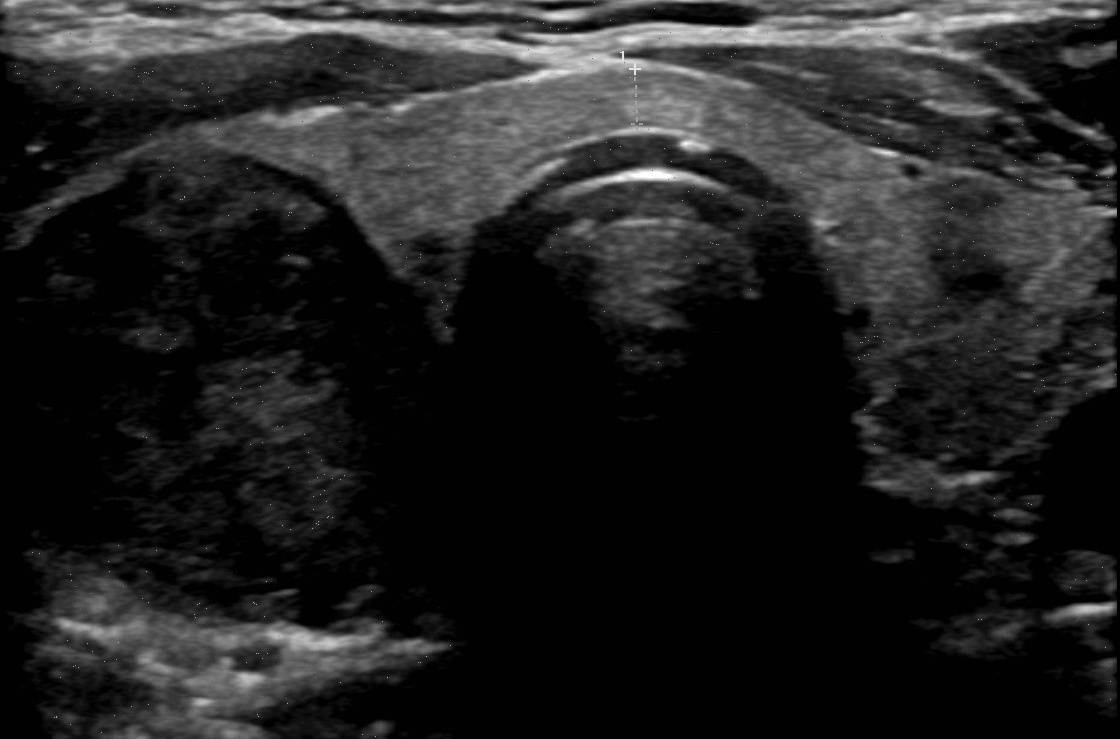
B-mode thyroid ultrasound.
Calipers are visible.
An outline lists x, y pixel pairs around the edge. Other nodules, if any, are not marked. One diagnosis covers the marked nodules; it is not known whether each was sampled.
Findings: Two nodules are marked, from left to right: [7, 243, 0, 478, 64, 544, 141, 596, 230, 625, 288, 614, 329, 630, 381, 619, 457, 633, 448, 343, 339, 187, 227, 141, 128, 157]; [907, 154, 885, 210, 934, 252, 919, 288, 970, 320, 1039, 279, 1017, 265, 1011, 194].
Recorded diagnosis: malignant, recorded for the image as a whole.